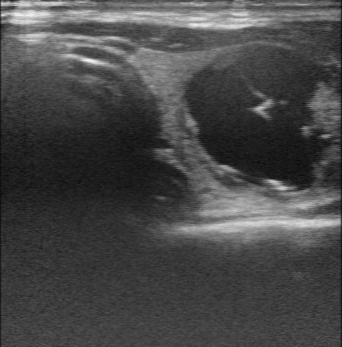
B-mode ultrasound of the thyroid.
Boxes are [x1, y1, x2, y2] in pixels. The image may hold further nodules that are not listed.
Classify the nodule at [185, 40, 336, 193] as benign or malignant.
Benign.